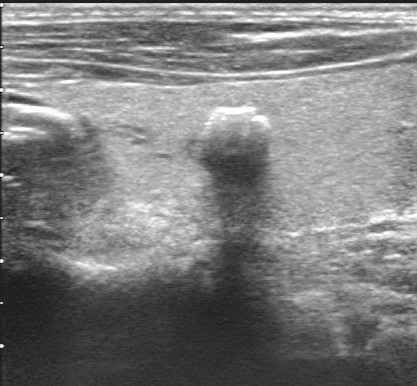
Grey-scale thyroid ultrasound image.
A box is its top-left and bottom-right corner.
There is a thyroid nodule at (198, 101), (273, 151). It was benign on biopsy.